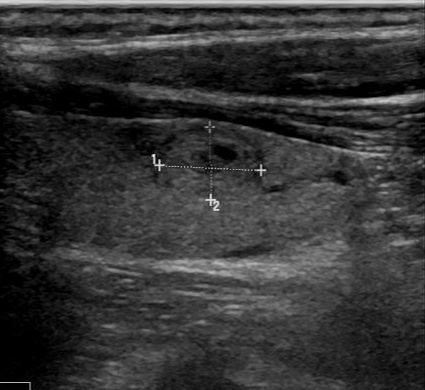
Grey-scale thyroid ultrasound image.
Calipers have been placed.
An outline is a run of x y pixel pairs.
Findings: A focal thyroid nodule is seen at 149 163 152 182 159 190 194 199 248 198 260 188 263 177 261 143 241 130 208 119 195 119 173 129 156 149. It spans about a quarter of the image width.
Cytology: malignant.